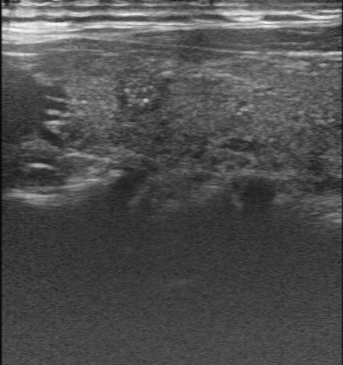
Thyroid sonogram, B-mode.
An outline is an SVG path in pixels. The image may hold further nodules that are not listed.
Thyroid nodule: M111 80L110 91L113 100L121 107L130 112L151 110L167 101L169 92V78L149 68L129 65L115 72Z. Needle biopsy: malignant.